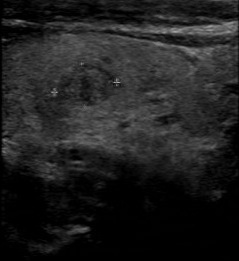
Thyroid sonogram, B-mode.
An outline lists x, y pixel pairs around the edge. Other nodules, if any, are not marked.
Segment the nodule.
[54, 75, 54, 93, 60, 101, 69, 104, 85, 106, 106, 101, 113, 88, 110, 73, 102, 67, 69, 65, 60, 68]
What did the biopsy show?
Cytology from needle biopsy was benign.